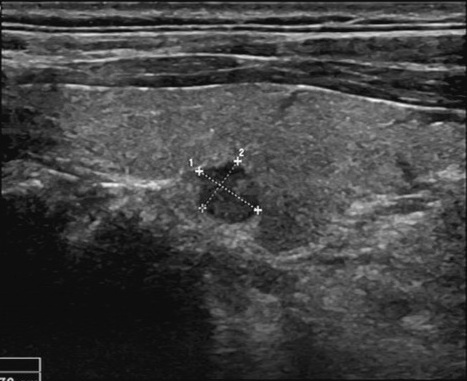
B-mode thyroid ultrasound.
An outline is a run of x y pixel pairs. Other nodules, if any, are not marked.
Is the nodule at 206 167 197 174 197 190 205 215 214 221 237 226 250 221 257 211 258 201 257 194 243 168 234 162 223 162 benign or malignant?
Benign.